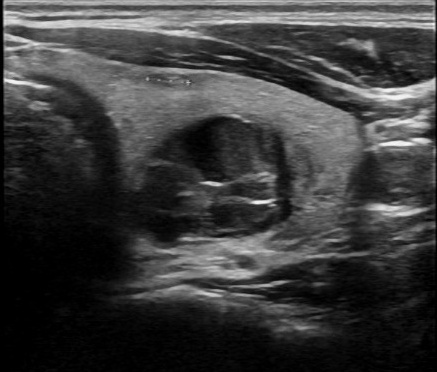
Thyroid sonogram, B-mode.
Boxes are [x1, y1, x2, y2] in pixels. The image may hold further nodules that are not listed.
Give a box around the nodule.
[135, 117, 292, 243]
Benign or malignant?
Biopsy result: benign.